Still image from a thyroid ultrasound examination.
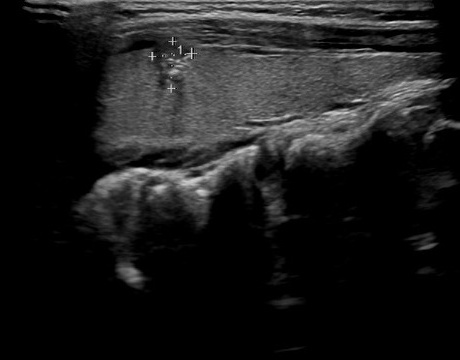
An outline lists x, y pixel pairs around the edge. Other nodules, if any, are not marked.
{"nodules": [{"outline": [163, 39, 154, 45, 149, 55, 152, 72, 159, 83, 173, 89, 188, 76, 194, 59, 189, 48, 179, 40]}], "recorded_diagnosis": "malignant"}